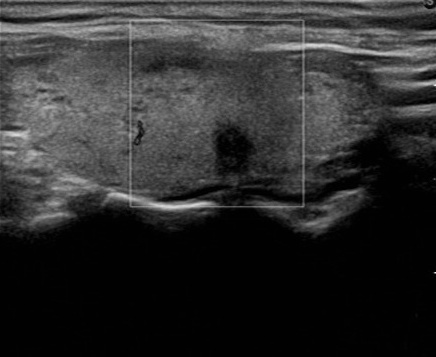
Ultrasound image of the thyroid gland.
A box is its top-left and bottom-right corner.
Findings: A nodule is marked at (207, 112), (258, 178).
Cytology: malignant.